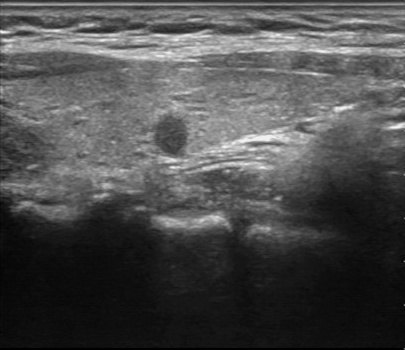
Thyroid sonogram, B-mode.
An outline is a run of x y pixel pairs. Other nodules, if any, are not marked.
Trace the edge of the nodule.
170 111 158 117 151 124 151 141 163 154 174 159 181 157 188 149 191 134 188 123 184 116
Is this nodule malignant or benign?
Recorded diagnosis: malignant.